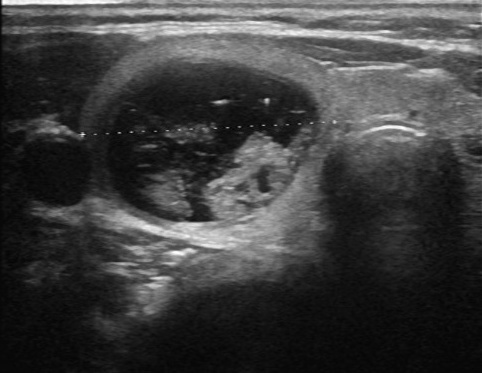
Neck ultrasound showing the thyroid, grey scale.
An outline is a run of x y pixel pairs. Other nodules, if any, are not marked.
nodule: 113 94 103 124 115 186 122 200 138 211 177 223 221 222 274 207 299 176 323 125 320 106 297 81 221 58 159 58 135 71
biopsy: benign